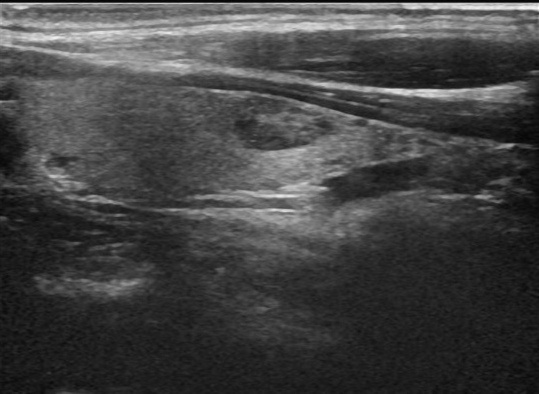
Neck ultrasound showing the thyroid, grey scale.
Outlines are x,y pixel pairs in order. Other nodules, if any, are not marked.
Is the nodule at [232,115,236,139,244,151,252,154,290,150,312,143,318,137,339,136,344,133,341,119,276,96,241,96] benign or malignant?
Benign.